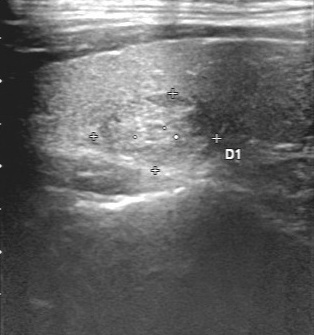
Neck ultrasound showing the thyroid, grey scale.
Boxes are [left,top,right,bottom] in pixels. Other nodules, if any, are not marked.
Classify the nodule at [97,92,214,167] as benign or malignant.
Needle biopsy: benign.